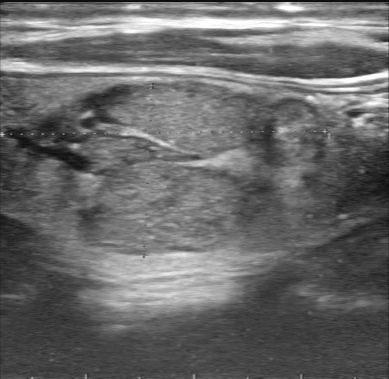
Grey-scale thyroid ultrasound image.
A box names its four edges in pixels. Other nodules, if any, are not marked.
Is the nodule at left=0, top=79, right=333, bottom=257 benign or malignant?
It was malignant on biopsy.